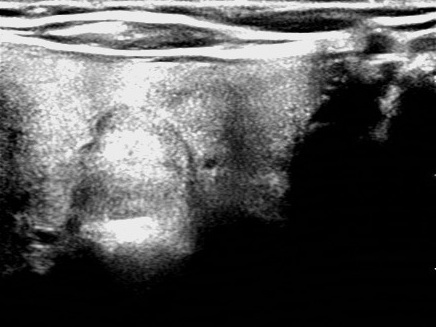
Still image from a thyroid ultrasound examination.
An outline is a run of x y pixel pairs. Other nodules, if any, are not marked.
Biopsy-proven benign nodule at 107 111 80 160 73 182 74 196 84 207 111 216 142 216 167 208 182 193 190 163 176 130 140 109.